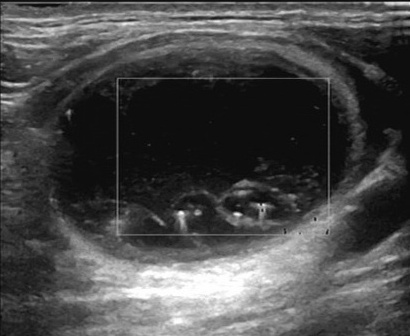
Still image from a thyroid ultrasound examination.
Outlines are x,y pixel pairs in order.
Benign nodule (needle biopsy): [350,108,312,68,251,50,178,49,100,74,62,104,52,124,59,214,73,240,111,259,196,260,266,242,316,216,345,183,356,152].